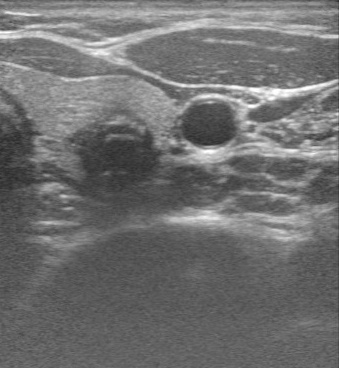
Thyroid sonogram, B-mode.
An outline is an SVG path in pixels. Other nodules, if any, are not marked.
Finding: A focal thyroid nodule is seen at M133 106L105 108L68 133L64 139L65 149L79 159L74 167L80 173L79 180L90 193L105 196L127 195L148 190L159 183L166 151L159 147L145 116Z.
Biopsy outcome: malignant.